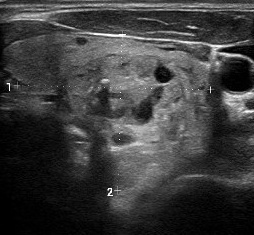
Still image from a thyroid ultrasound examination.
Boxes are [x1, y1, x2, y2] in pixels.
Nodule: [54, 50, 207, 161]
Biopsy result: benign